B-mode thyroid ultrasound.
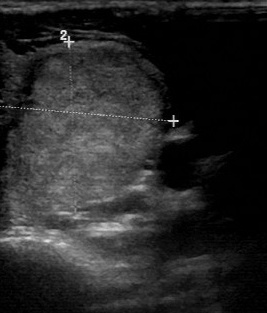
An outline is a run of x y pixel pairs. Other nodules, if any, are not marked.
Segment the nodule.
122 51 73 46 41 60 28 85 26 106 5 138 1 188 7 198 47 212 93 211 144 176 162 136 165 111 153 79 138 61
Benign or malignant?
Benign.